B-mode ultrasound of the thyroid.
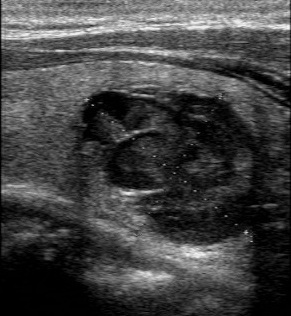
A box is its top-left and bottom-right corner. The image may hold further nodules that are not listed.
Findings: The nodule is at (66, 74), (279, 249).
Cytology: benign.